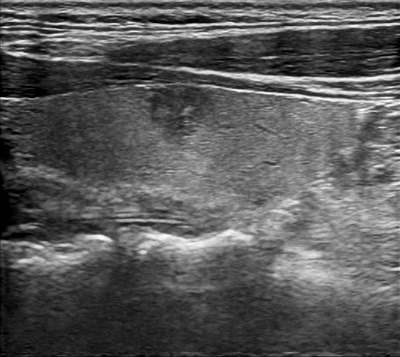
B-mode ultrasound of the thyroid.
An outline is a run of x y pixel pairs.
There is a thyroid nodule at 150 98 150 113 156 126 167 137 181 139 195 133 205 126 211 114 210 98 199 90 189 88 167 88 158 91. Its width is about a sixth of the image's. Biopsy result: benign.